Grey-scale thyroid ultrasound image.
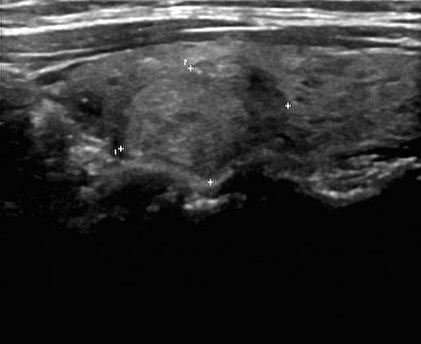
Calipers have been placed.
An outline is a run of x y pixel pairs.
The nodule is at 289 93 270 71 247 59 218 57 177 65 142 85 132 96 117 154 145 164 181 169 204 182 217 182 250 164 271 145 288 118. Malignant on needle biopsy.